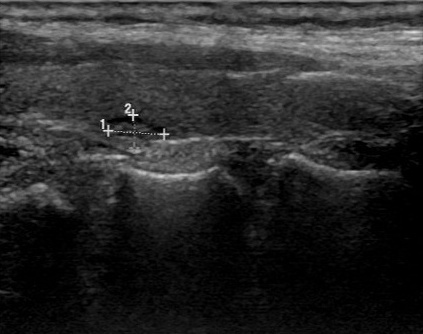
Grey-scale thyroid ultrasound image.
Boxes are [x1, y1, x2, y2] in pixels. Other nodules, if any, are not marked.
{"nodules": [{"box": [105, 115, 166, 149]}], "biopsy": "benign"}